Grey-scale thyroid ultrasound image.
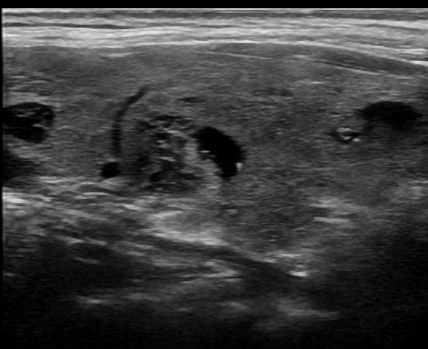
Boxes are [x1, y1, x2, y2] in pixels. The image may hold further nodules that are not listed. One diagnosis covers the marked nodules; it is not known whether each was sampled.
{"nodules": [{"box": [3, 102, 61, 192]}, {"box": [100, 76, 246, 200]}, {"box": [324, 99, 424, 148]}], "recorded_diagnosis": "benign"}